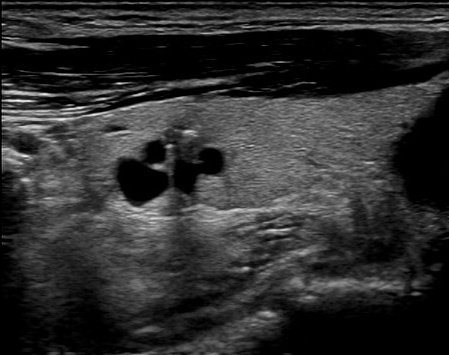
Still image from a thyroid ultrasound examination.
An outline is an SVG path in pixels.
Location: M220 142L207 128L186 122L170 126L154 134L116 162L113 176L117 191L128 203L136 206L167 207L199 200L221 184L226 175L228 161Z
Cytology: malignant